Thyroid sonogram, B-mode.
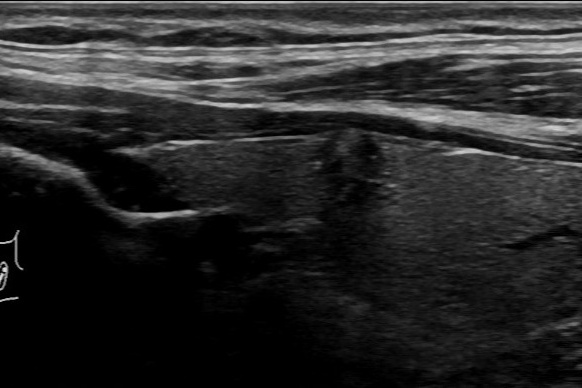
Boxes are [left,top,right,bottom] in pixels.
Thyroid nodule: [303,126,403,210]. Malignant on needle biopsy.